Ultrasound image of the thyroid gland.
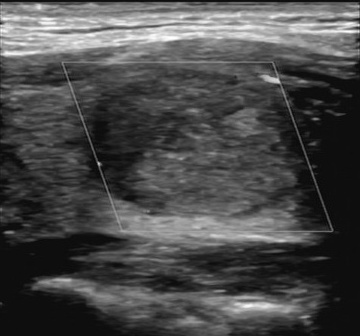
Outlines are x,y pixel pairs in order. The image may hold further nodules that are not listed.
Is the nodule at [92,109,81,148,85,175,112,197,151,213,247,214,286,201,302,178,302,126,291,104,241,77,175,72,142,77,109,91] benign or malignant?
Benign.